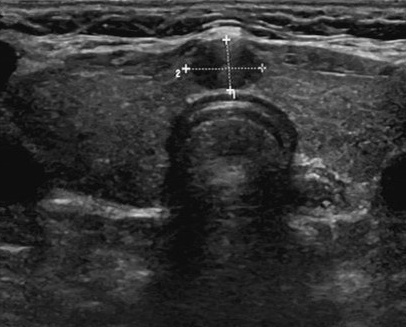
Still image from a thyroid ultrasound examination.
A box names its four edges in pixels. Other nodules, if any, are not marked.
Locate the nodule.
left=189, top=39, right=271, bottom=91
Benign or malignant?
Benign.